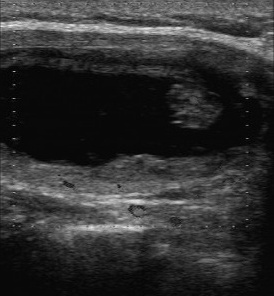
Neck ultrasound showing the thyroid, grey scale.
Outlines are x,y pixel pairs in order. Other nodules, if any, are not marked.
There is a thyroid nodule at [0,32,0,174,16,186,64,198,222,207,250,199,272,176,274,60,218,39,177,34]. Cytology from needle biopsy was benign.